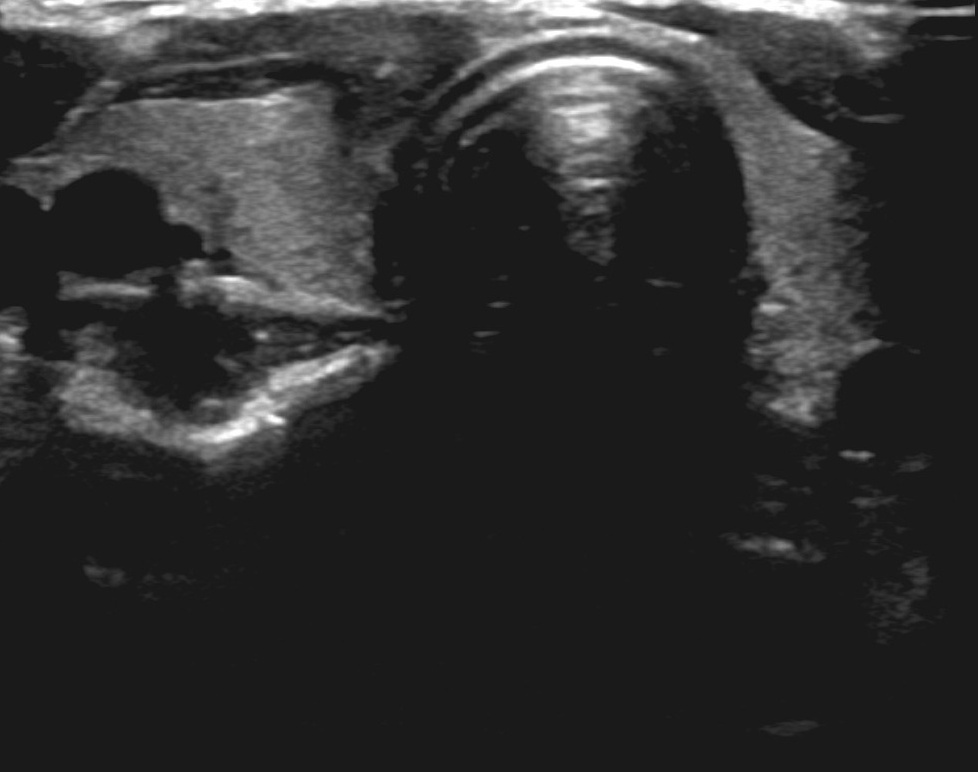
B-mode thyroid ultrasound.
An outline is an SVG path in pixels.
There is a thyroid nodule at M474 43L449 38L421 44L362 68L339 91L334 109L340 125L371 134L395 122L415 109L456 68L477 56Z. Recorded diagnosis: malignant.